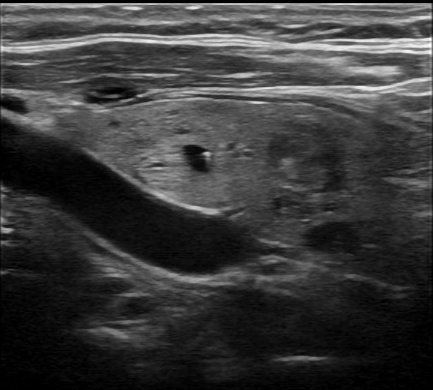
Thyroid sonogram, B-mode.
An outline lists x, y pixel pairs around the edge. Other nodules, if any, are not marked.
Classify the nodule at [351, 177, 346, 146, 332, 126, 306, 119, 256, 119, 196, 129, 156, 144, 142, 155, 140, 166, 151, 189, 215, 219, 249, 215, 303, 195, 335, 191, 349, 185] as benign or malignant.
Benign.